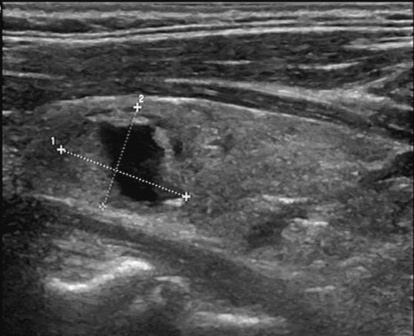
Still image from a thyroid ultrasound examination.
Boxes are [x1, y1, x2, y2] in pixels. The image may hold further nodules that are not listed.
{"nodules": [{"box": [61, 109, 196, 213]}], "biopsy": "benign"}